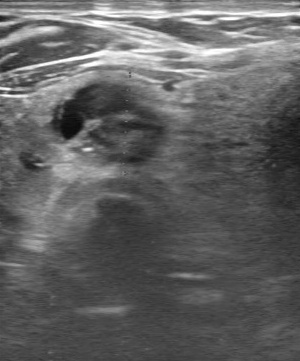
B-mode thyroid ultrasound.
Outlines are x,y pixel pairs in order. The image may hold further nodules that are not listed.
Finding: A focal thyroid nodule is seen at [60,84,49,119,53,139,62,159,86,172,115,180,139,178,157,168,182,143,183,111,165,89,153,82,117,70,89,70,73,74].
Biopsy outcome: benign.